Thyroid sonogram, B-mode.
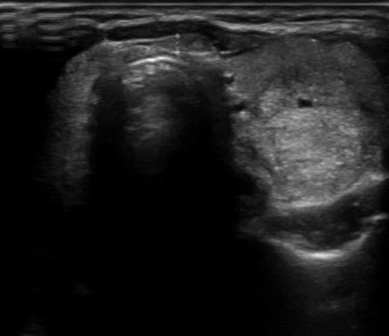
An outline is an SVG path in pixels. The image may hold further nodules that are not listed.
Thyroid nodule: M345 56L312 53L285 60L232 104L234 154L241 168L268 189L267 200L274 209L330 207L350 196L373 170L378 125L370 106L369 83Z. It spans about two fifths of the image width. Biopsy result: benign.